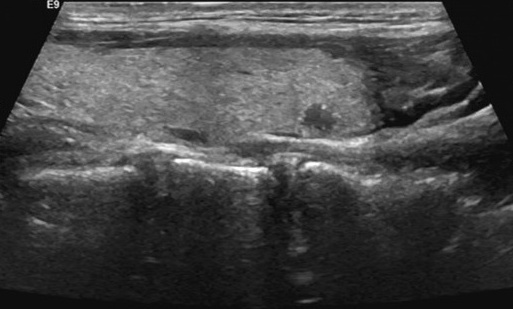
B-mode thyroid ultrasound.
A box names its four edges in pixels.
There is a thyroid nodule at left=300, top=103, right=335, bottom=136. Recorded diagnosis: malignant.